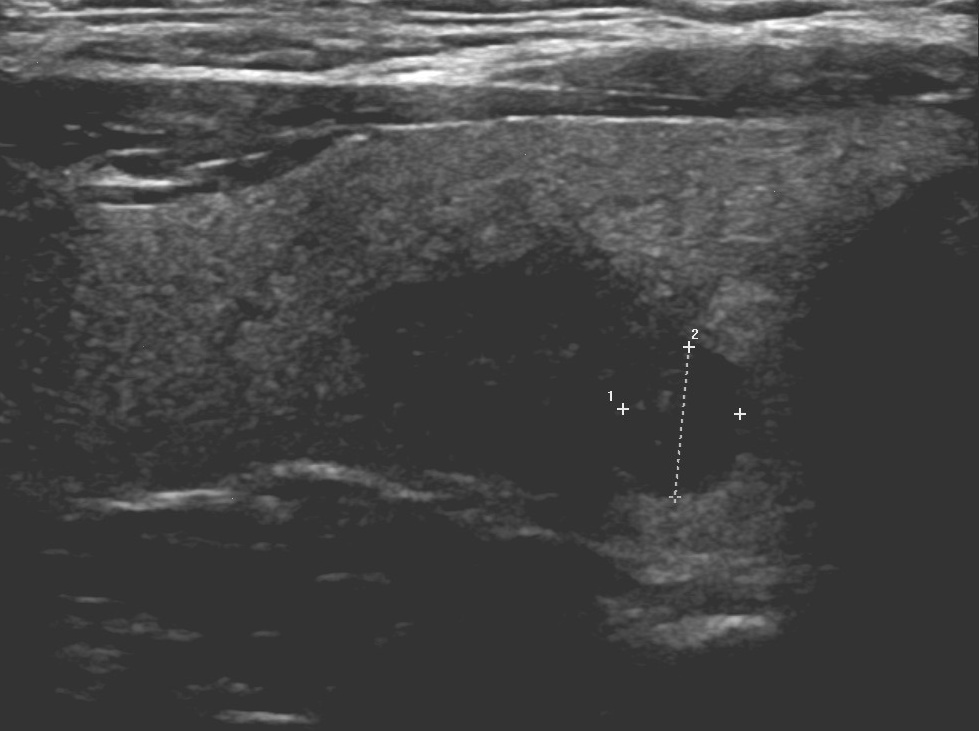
Thyroid sonogram, B-mode.
Calipers have been placed.
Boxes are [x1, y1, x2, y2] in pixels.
Malignant nodule (needle biopsy): [339, 232, 746, 494].